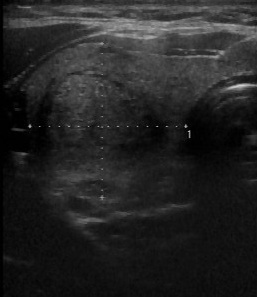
Still image from a thyroid ultrasound examination.
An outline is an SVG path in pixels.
There is a thyroid nodule at M82 70L67 75L57 85L46 111V141L51 151L58 156L101 171L115 165L130 152L143 126L144 109L141 97L119 77L105 70Z. Needle biopsy: benign.